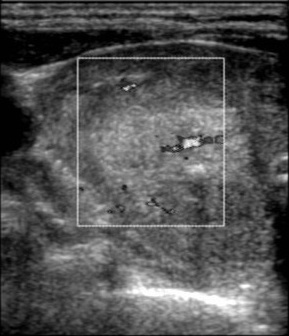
Thyroid ultrasound.
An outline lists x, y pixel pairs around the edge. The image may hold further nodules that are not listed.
{"nodules": [{"outline": [81, 122, 81, 152, 89, 187, 115, 213, 159, 222, 226, 222, 268, 207, 265, 180, 230, 98, 192, 81, 135, 79, 96, 97]}], "biopsy": "benign"}